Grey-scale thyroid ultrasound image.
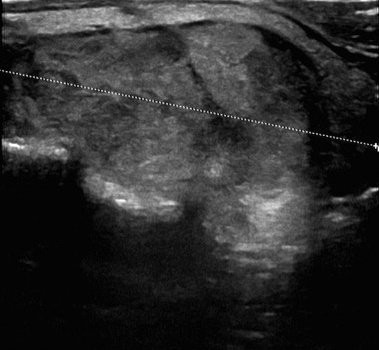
The image carries calipers.
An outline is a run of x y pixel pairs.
Findings: Thyroid nodule: 3 48 2 82 25 125 137 191 303 205 354 193 379 171 375 98 309 46 268 26 200 20 75 29.
Cytology: malignant.